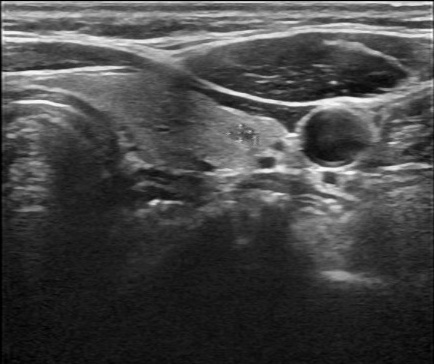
Thyroid sonogram, B-mode.
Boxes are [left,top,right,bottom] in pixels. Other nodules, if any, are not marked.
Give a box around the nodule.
[226,122,255,142]
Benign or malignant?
The diagnosis on record is benign.